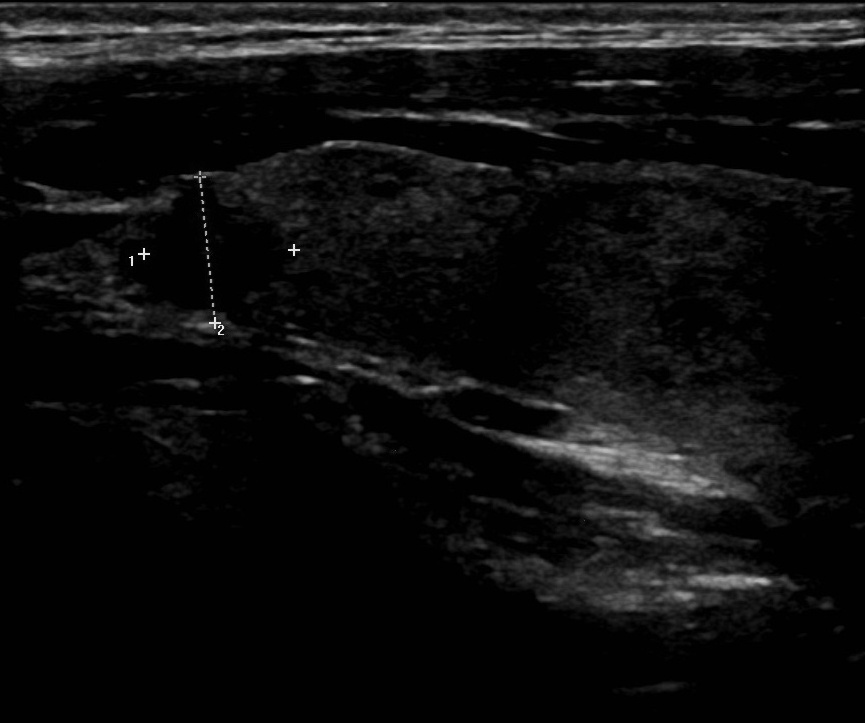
Neck ultrasound showing the thyroid, grey scale.
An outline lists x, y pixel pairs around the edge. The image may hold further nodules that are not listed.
{"nodules": [{"outline": [105, 234, 114, 265, 111, 286, 115, 296, 149, 308, 168, 302, 184, 311, 223, 310, 235, 326, 284, 269, 286, 247, 277, 229, 265, 217, 224, 198, 216, 184, 200, 175, 164, 205, 146, 206]}], "biopsy": "malignant"}